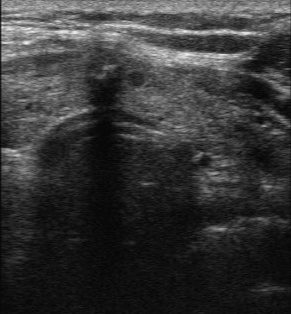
B-mode ultrasound of the thyroid.
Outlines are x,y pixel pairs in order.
nodule: [86,58,82,67,86,82,112,85,129,93,141,92,147,85,147,67,146,64,140,59,108,47,99,47,93,50]
biopsy: malignant